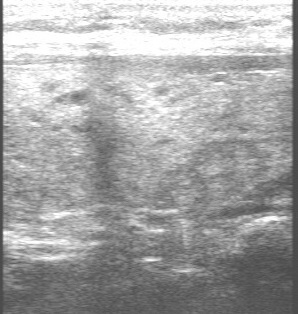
Neck ultrasound showing the thyroid, grey scale.
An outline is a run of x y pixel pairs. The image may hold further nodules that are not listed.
The nodule is at 259 151 246 143 214 141 206 145 166 178 159 192 163 205 172 213 189 216 232 215 249 209 260 201 266 189 267 168. It was benign on biopsy.